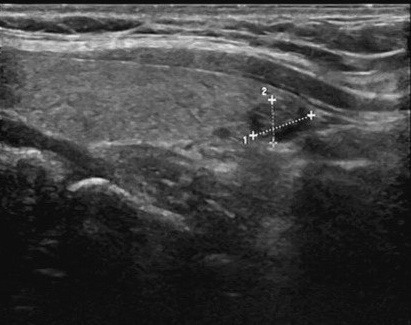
B-mode thyroid ultrasound.
Calipers have been placed.
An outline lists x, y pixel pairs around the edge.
Findings: A focal thyroid nodule is seen at [312, 114, 307, 105, 290, 99, 264, 100, 248, 109, 243, 115, 244, 127, 249, 136, 270, 143, 288, 143, 299, 137, 310, 128].
Cytology: benign.